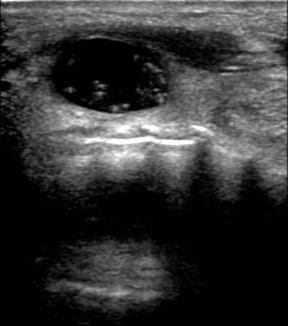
B-mode thyroid ultrasound.
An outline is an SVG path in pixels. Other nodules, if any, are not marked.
Benign nodule (needle biopsy): M48 65V89L53 96L72 106L96 113L122 117L153 112L162 106L169 93V63L158 51L142 44L101 36L73 38L61 45Z.